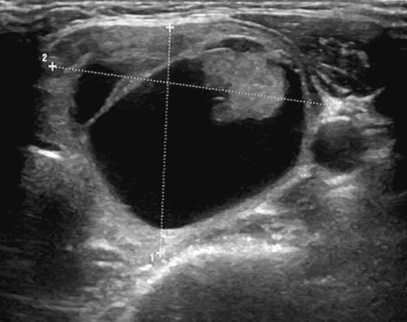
Grey-scale thyroid ultrasound image.
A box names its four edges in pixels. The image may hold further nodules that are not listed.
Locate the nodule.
left=68, top=22, right=308, bottom=228
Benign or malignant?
Cytology from needle biopsy was benign.